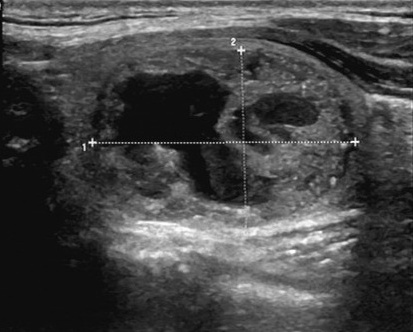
B-mode thyroid ultrasound.
Calipers are visible.
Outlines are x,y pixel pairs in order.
A nodule is marked at [99,82,86,117,84,169,107,202,131,216,252,233,315,210,348,167,351,125,332,80,281,53,218,45,154,48,115,62]. It spans about two thirds of the image width. It was benign on biopsy.